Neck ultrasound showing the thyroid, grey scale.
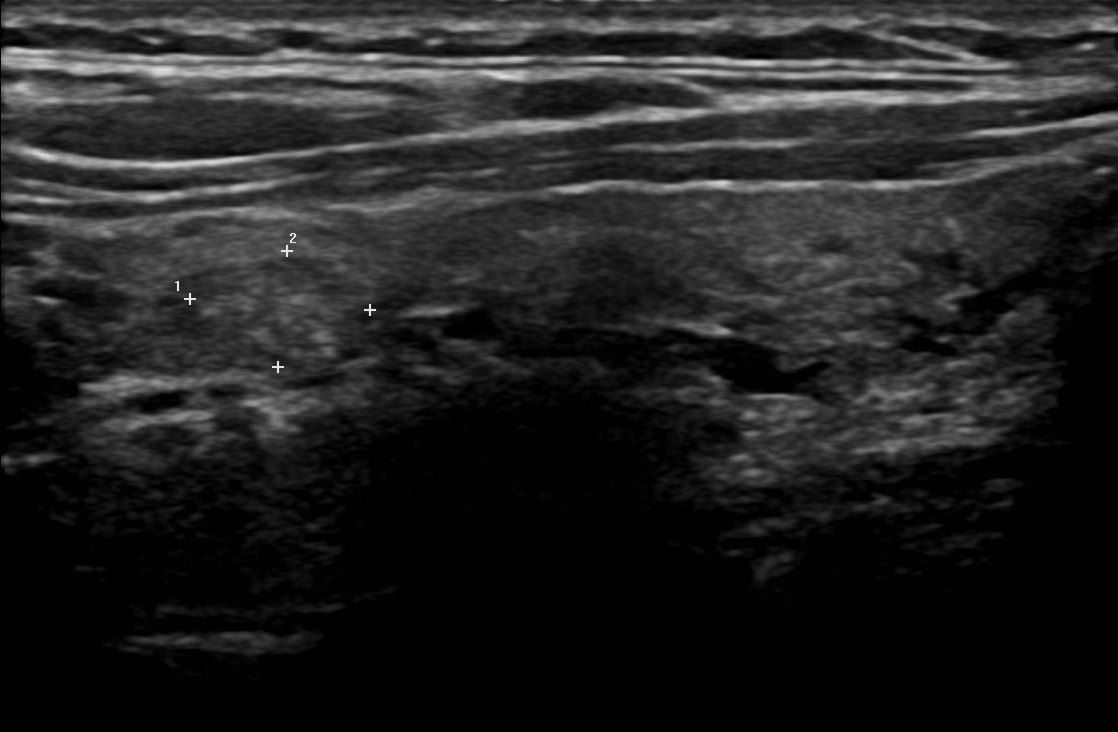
Calipers are visible.
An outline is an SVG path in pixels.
Finding: The nodule is at M377 355L381 317L372 282L326 258L290 248L191 267L170 279L156 303L172 326L204 350L244 369L311 379L341 375L349 359Z.
Biopsy outcome: benign.